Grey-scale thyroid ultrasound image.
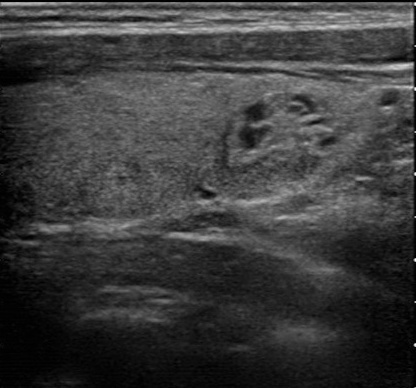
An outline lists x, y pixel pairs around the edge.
Biopsy-proven malignant nodule at [328, 99, 313, 91, 273, 91, 236, 104, 226, 140, 228, 154, 225, 165, 232, 169, 242, 169, 261, 161, 267, 155, 321, 160, 337, 146, 342, 135, 338, 118].